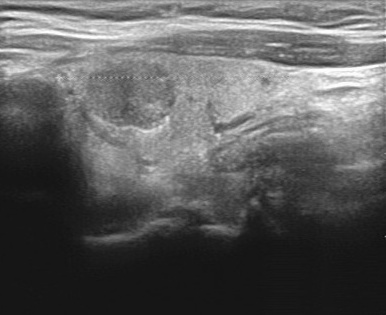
Grey-scale thyroid ultrasound image.
Calipers are visible.
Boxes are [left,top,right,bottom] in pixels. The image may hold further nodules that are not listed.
Location: [84,56,182,131]
Cytology: benign